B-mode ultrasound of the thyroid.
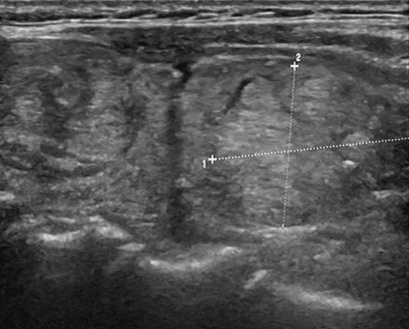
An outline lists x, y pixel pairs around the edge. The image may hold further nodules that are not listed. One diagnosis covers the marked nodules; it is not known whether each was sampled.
{"nodules": [{"outline": [120, 65, 91, 59, 56, 63, 25, 95, 5, 129, 4, 153, 20, 180, 69, 180, 110, 169, 140, 139, 141, 93]}, {"outline": [226, 90, 207, 132, 218, 189, 259, 228, 330, 221, 371, 203, 409, 143, 409, 127, 399, 107, 364, 77, 325, 69, 252, 70]}], "recorded_diagnosis": "benign"}